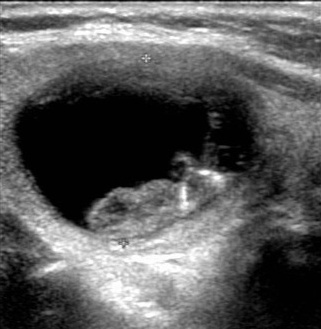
Thyroid sonogram, B-mode.
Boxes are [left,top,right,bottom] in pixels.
A nodule is marked at [6,55,268,245]. Biopsy result: malignant.